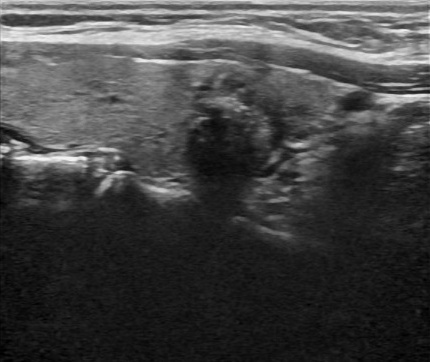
B-mode thyroid ultrasound.
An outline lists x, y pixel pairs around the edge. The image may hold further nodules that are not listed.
Biopsy-proven malignant nodule at [190, 77, 189, 106, 171, 122, 172, 131, 183, 136, 181, 165, 190, 184, 211, 210, 250, 218, 275, 233, 288, 233, 290, 213, 305, 195, 307, 177, 321, 162, 386, 136, 395, 115, 362, 90, 288, 69, 222, 63, 207, 74]. Its width is about half of the image's.